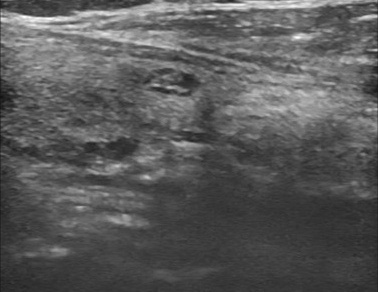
Still image from a thyroid ultrasound examination.
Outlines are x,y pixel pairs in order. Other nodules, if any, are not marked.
There is a thyroid nodule at [218,113,202,80,178,69,122,63,106,79,86,75,31,82,0,79,0,149,46,169,101,170,124,166,158,142,207,143,216,137]. It spans about three fifths of the image width. Needle biopsy: benign.